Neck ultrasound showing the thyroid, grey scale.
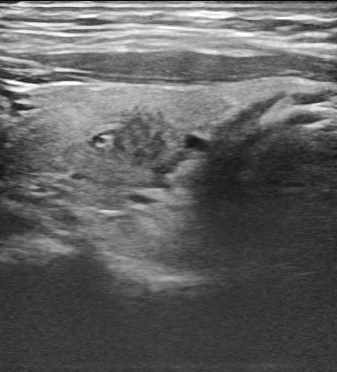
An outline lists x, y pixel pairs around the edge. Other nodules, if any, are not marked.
{"nodules": [{"outline": [0, 191, 11, 206, 57, 229, 74, 232, 108, 227, 170, 199, 214, 146, 207, 135, 155, 107, 124, 101, 59, 100, 16, 116, 2, 128]}], "biopsy": "benign"}